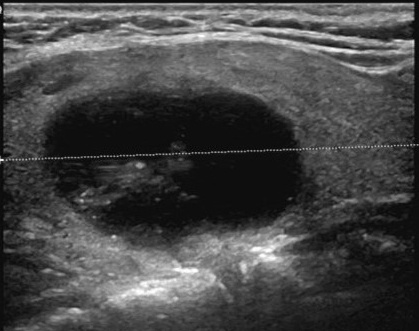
B-mode thyroid ultrasound.
Calipers are visible.
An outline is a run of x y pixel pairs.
Location: 36 123 37 163 53 198 132 254 174 257 190 236 255 236 275 226 303 192 307 168 298 124 268 99 200 74 179 74 160 85 151 72 141 71 126 86 69 97
Cytology: benign